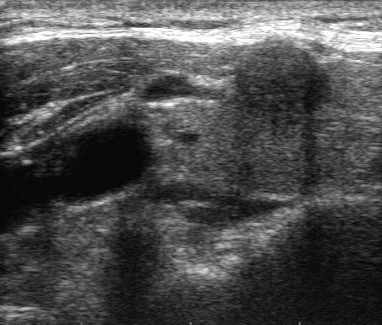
B-mode ultrasound of the thyroid.
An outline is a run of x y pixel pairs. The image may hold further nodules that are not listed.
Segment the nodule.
240 52 231 75 232 87 241 103 252 112 267 116 309 116 321 112 331 101 332 83 327 69 303 49 289 42 266 41 248 44
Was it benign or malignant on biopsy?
Needle biopsy: malignant.